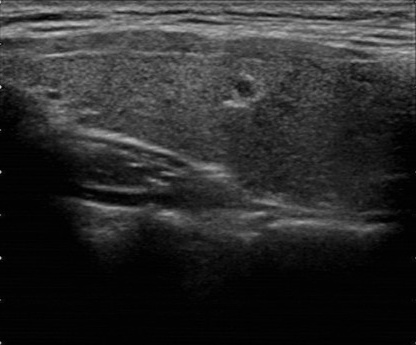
Grey-scale thyroid ultrasound image.
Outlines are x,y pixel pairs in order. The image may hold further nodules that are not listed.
nodule: [260,78,245,70,235,74,232,81,231,97,229,99,221,101,232,108,248,107,254,101,261,100,265,95,265,90]
diagnosis: malignant